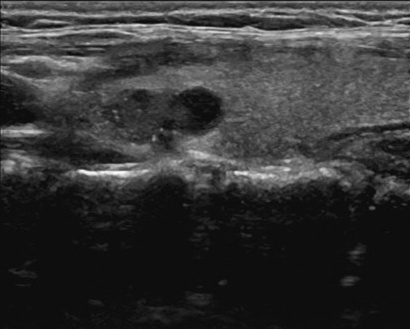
B-mode ultrasound of the thyroid.
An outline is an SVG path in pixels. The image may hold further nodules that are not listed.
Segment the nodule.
M227 106L224 97L203 84L189 85L180 90L172 87H123L105 100L98 116L106 124L107 137L126 145L148 146L152 154L163 159L186 161L189 146L223 123Z
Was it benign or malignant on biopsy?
Cytology from needle biopsy was malignant.